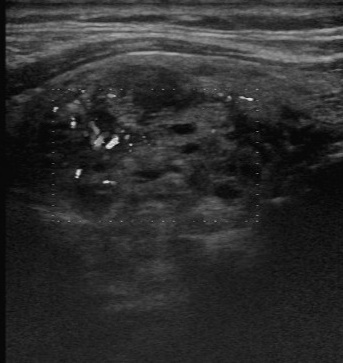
Thyroid ultrasound.
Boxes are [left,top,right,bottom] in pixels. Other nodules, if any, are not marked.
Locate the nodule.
[9,51,326,215]
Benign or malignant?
Benign.